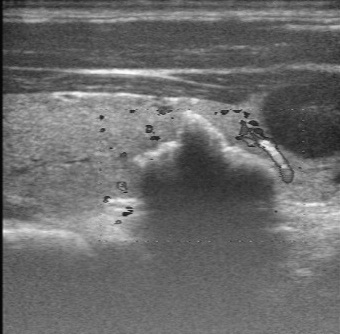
Ultrasound image of the thyroid gland.
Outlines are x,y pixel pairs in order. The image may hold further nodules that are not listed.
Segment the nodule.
[114,166,116,178,126,191,138,197,227,201,262,196,279,190,292,171,287,159,258,122,235,109,219,107,174,109,143,122,123,141]
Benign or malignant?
It was benign on biopsy.